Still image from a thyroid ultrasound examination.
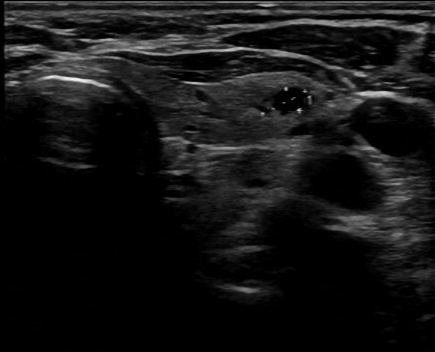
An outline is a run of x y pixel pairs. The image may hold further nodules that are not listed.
A small thyroid nodule at 263 100 269 104 276 113 285 117 306 110 313 103 320 98 313 95 309 89 291 81 280 82, recorded as benign.